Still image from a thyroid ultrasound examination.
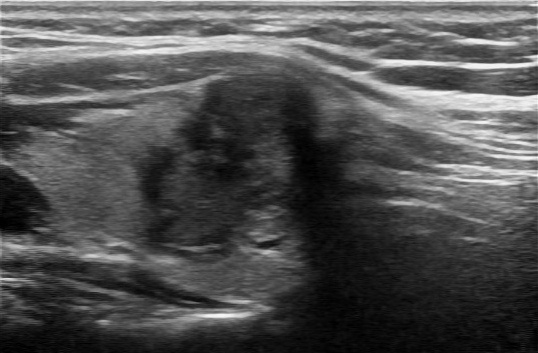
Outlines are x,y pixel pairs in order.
Location: [162,91,182,109,168,130,127,159,141,203,127,220,132,243,148,256,179,257,187,267,229,262,238,247,276,251,315,270,328,260,350,206,347,137,325,132,325,107,309,85,281,67,243,60,192,90]
Cytology: malignant